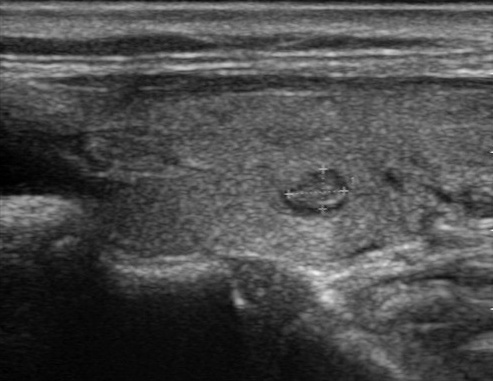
Grey-scale thyroid ultrasound image.
Calipers are visible.
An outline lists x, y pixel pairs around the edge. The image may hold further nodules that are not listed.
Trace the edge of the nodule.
[275, 189, 276, 198, 288, 212, 307, 218, 329, 217, 341, 214, 352, 202, 353, 186, 342, 173, 329, 168, 314, 168, 306, 171, 306, 178, 293, 184]
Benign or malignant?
Benign.